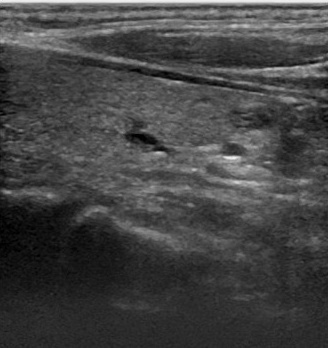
Still image from a thyroid ultrasound examination.
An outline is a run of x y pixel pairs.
Ultrasound: Thyroid nodule: 125 123 122 129 122 133 125 142 129 146 145 152 160 153 168 156 175 155 176 152 166 136 164 130 156 124 139 118 132 119. It spans about a sixth of the image width.
Biopsy: benign.